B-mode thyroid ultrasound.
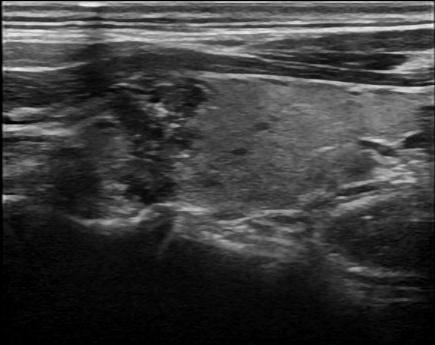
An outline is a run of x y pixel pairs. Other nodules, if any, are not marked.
Findings: Thyroid nodule: 228 99 206 81 142 68 124 82 56 112 72 132 48 142 40 169 49 204 80 221 138 216 184 203 185 189 174 176 183 160 205 154 209 137 187 124 224 107.
Cytology: malignant.